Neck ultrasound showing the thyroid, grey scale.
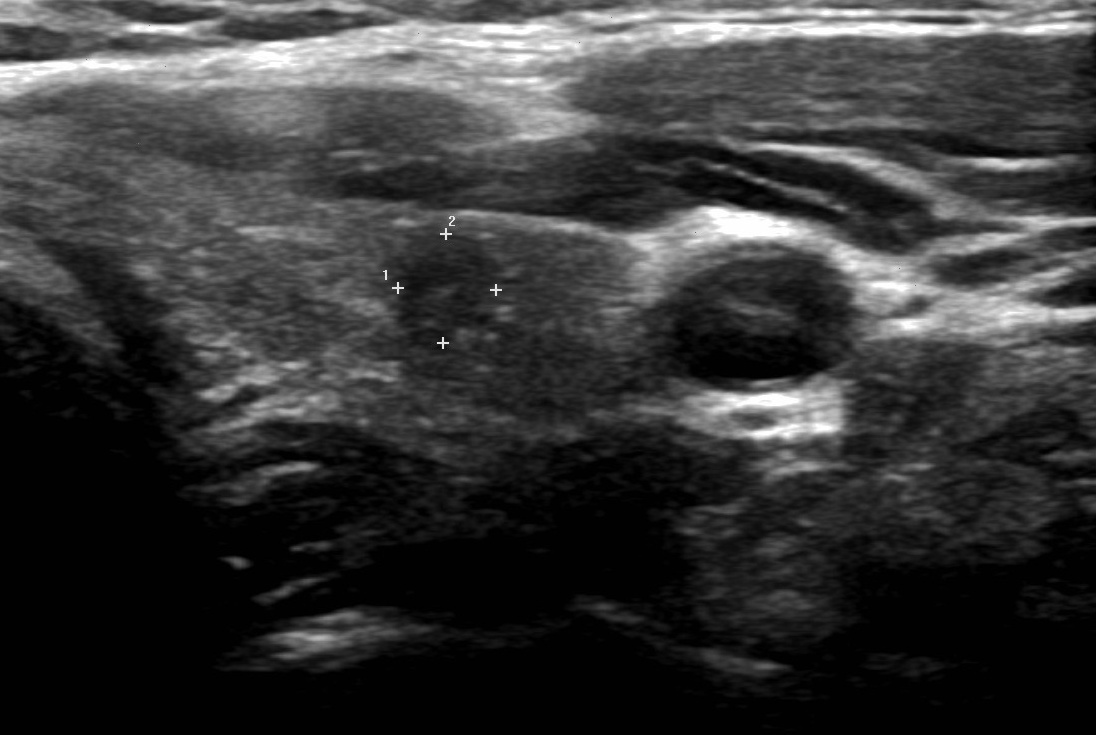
Calipers have been placed.
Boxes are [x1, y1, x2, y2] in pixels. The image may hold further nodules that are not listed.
Findings: A focal thyroid nodule is seen at [367, 221, 525, 360].
Cytology: malignant.